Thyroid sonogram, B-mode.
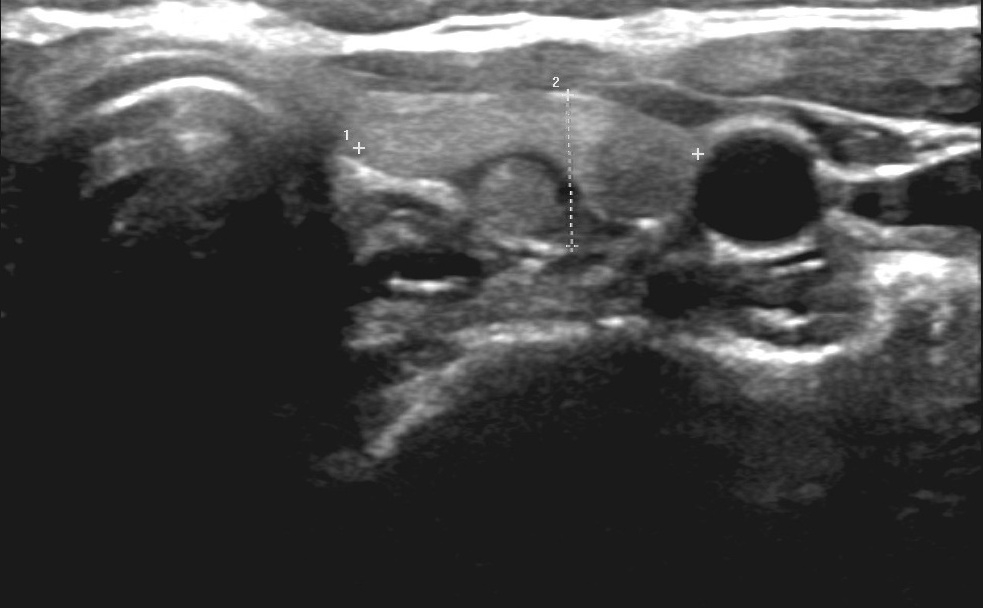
Calipers are visible.
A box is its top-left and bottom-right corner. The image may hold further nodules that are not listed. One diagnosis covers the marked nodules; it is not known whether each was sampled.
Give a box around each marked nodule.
There are two marked nodules (left to right): (462, 146), (592, 235); (593, 116), (694, 218).
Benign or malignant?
The diagnosis recorded for this image is benign.